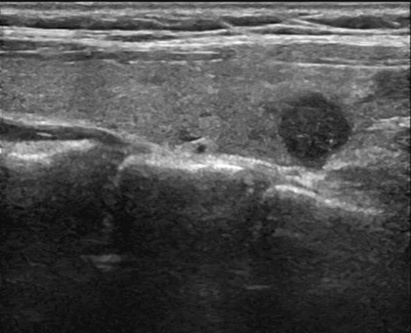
Still image from a thyroid ultrasound examination.
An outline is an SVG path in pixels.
Finding: The nodule is at M253 103L255 112L271 123L272 133L280 139L287 162L311 173L323 174V166L345 150L353 136L355 123L349 108L337 96L327 91L312 88L295 94L277 95Z.
Biopsy outcome: malignant.